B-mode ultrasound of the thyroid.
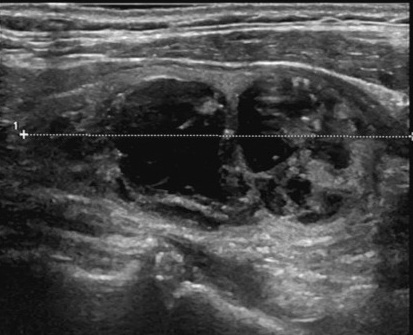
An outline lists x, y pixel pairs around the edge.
A nodule is marked at [13, 132, 23, 162, 54, 183, 205, 224, 312, 227, 340, 215, 361, 195, 372, 157, 365, 115, 351, 92, 299, 66, 123, 68, 36, 95]. Biopsy result: benign.